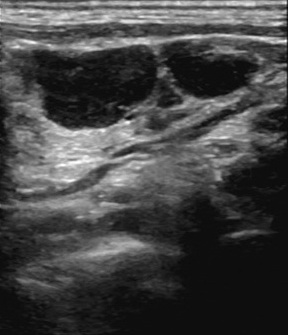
Still image from a thyroid ultrasound examination.
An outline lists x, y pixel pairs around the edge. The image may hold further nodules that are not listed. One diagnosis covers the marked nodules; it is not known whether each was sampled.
nodule 1: [147, 39, 45, 53, 31, 51, 27, 73, 52, 121, 63, 128, 103, 128, 123, 124, 144, 109, 157, 83, 160, 62]
nodule 2: [164, 44, 164, 61, 168, 77, 178, 91, 192, 103, 222, 99, 240, 91, 252, 76, 248, 49, 236, 41, 180, 41]
diagnosis: benign (for the image as a whole)